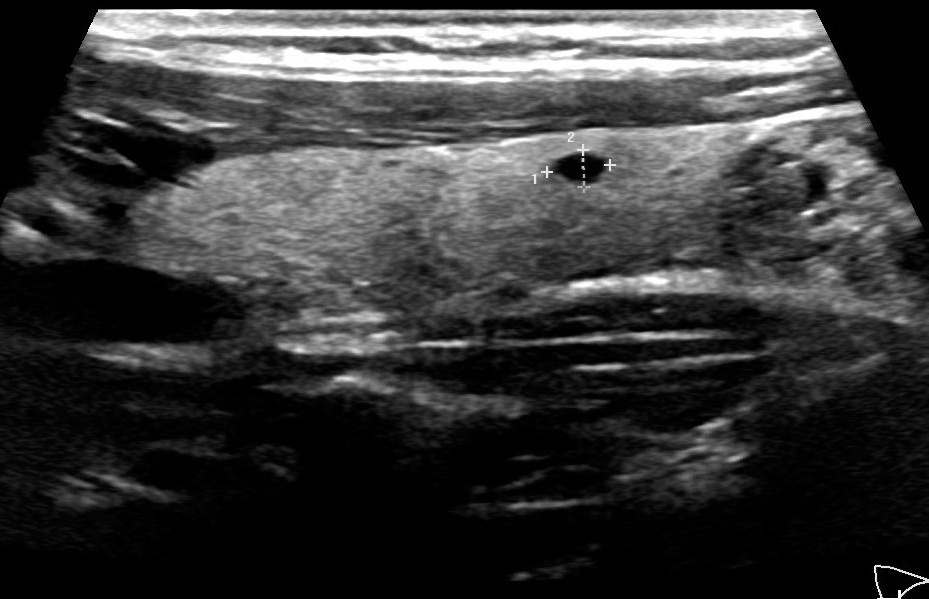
Still image from a thyroid ultrasound examination.
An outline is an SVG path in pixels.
A nodule is marked at M875 142L833 125L792 123L729 154L715 220L726 250L754 257L802 259L828 254L842 245L877 177Z. Its width is about a sixth of the image's. Needle biopsy: benign.